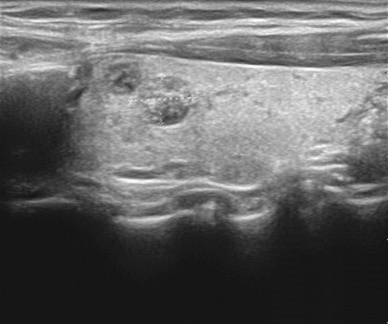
Thyroid sonogram, B-mode.
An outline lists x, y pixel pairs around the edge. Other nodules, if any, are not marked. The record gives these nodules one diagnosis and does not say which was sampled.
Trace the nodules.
One lobed outline is marked, which may hold touching nodules: [94, 69, 96, 77, 108, 90, 129, 97, 134, 96, 131, 107, 144, 122, 159, 125, 179, 123, 196, 105, 194, 87, 184, 75, 150, 74, 144, 64, 130, 58, 122, 61, 105, 61].
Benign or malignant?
The diagnosis recorded for this image is benign.